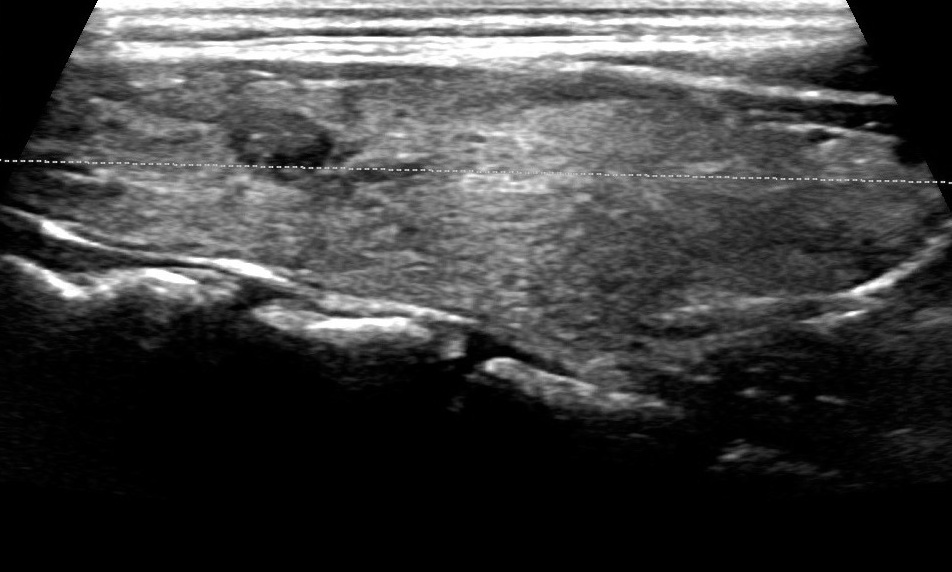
B-mode ultrasound of the thyroid.
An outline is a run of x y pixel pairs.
A thyroid nodule, malignant on biopsy, at 227 127 222 142 232 160 248 175 270 185 292 188 311 182 325 166 335 149 335 138 309 113 271 105 251 109 237 116.